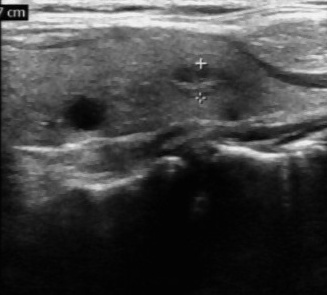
Grey-scale thyroid ultrasound image.
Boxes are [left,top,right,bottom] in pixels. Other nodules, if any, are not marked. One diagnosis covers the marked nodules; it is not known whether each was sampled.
There are two marked nodules (left to right): [60,95,115,130]; [167,60,233,100]. The diagnosis recorded for this image is benign.